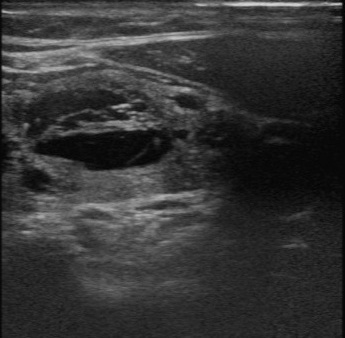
Still image from a thyroid ultrasound examination.
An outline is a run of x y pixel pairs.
Findings: Thyroid nodule: 23 101 21 156 33 169 57 178 127 180 151 174 175 155 185 134 177 102 164 87 136 74 110 71 58 74 36 84. It spans about half of the image width.
Cytology: benign.